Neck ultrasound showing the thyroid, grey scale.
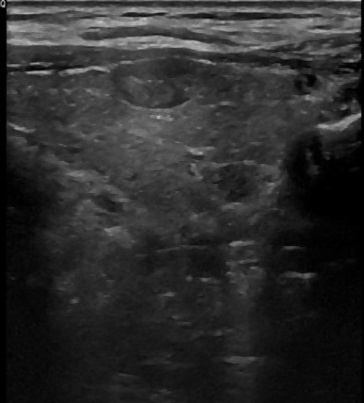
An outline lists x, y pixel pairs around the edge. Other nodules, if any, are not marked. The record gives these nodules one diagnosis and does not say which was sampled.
Two nodules are marked, from left to right: [108, 67, 107, 77, 119, 98, 135, 108, 151, 111, 175, 110, 190, 102, 216, 105, 229, 97, 234, 86, 231, 78, 236, 69, 176, 55, 136, 59]; [222, 164, 217, 177, 218, 188, 223, 193, 224, 199, 243, 205, 258, 195, 258, 180, 262, 166, 242, 161]. The diagnosis recorded for this image is benign.